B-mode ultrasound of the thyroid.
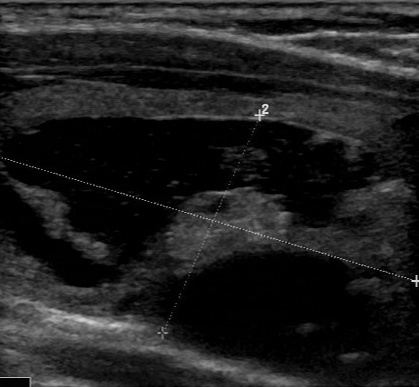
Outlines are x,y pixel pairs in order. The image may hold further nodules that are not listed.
A focal thyroid nodule is seen at [8,149,8,239,26,273,80,314,216,363,351,368,399,334,413,292,414,215,378,157,333,128,276,118,64,117,25,125]. It was benign on biopsy.